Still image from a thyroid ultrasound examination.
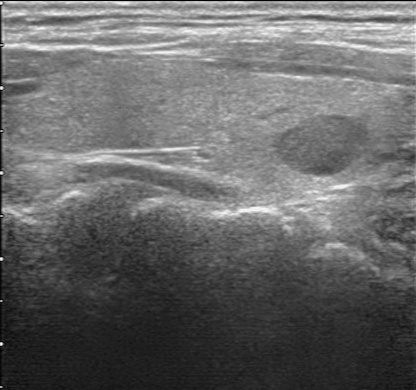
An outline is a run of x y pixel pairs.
nodule: 366 130 360 121 350 117 318 116 290 127 281 136 275 149 278 164 292 172 306 175 336 174 351 167 361 159 366 146
biopsy: benign